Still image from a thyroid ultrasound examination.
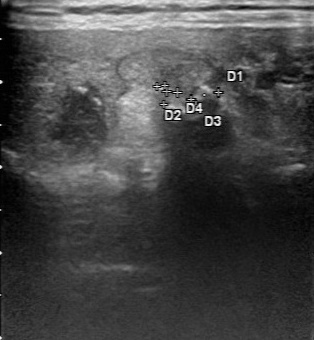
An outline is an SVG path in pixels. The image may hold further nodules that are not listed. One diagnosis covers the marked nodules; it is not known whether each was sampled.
Finding: Two nodules are marked, from left to right: M8 80L3 90L0 138L4 150L21 164L47 175L63 171L70 165L94 160L110 143V111L104 95L92 82L66 73H26Z; M196 45L138 44L116 57L112 63L116 88L113 116L119 145L159 154L168 149L171 131L179 122L199 121L220 109L226 95L228 66L220 57Z.
Diagnosis on record: malignant, recorded for the image as a whole.